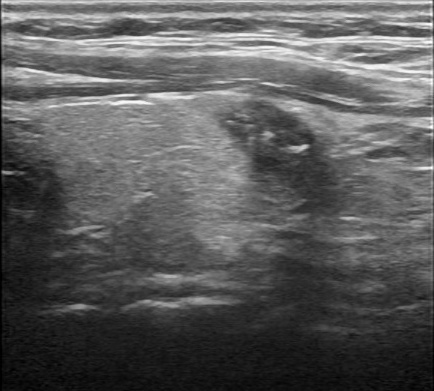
B-mode thyroid ultrasound.
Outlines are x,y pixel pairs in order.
Biopsy-proven malignant nodule at [226,112,223,130,231,149,248,165,262,172,276,174,296,170,310,162,318,151,318,142,306,119,291,106,273,101,249,102,234,106]. It spans about a fifth of the image width.